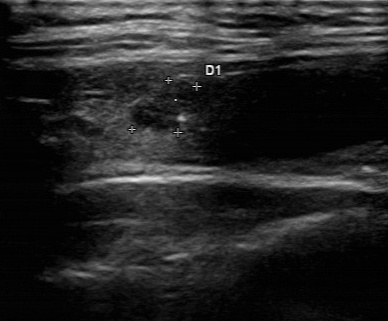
Thyroid sonogram, B-mode.
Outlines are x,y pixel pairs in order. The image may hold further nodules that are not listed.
A focal thyroid nodule is seen at [202,87,191,78,170,78,152,84,141,92,134,104,128,108,126,114,127,129,150,139,173,139,180,141,191,136,199,128,204,118,205,95]. Its width is about a fifth of the image's. Cytology from needle biopsy was benign.